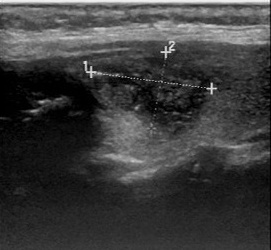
B-mode thyroid ultrasound.
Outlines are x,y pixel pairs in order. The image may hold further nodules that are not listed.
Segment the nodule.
[77,55,77,65,89,79,105,117,111,120,118,113,127,115,148,134,164,141,181,141,203,121,209,99,218,92,215,80,205,68,180,49,111,50]
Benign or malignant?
Cytology from needle biopsy was malignant.